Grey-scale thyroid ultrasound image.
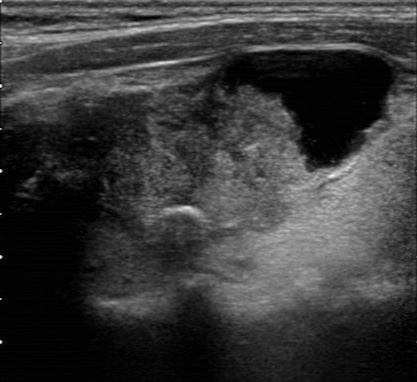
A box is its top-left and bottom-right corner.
There is a thyroid nodule at (92, 50), (396, 245). Needle biopsy: benign.